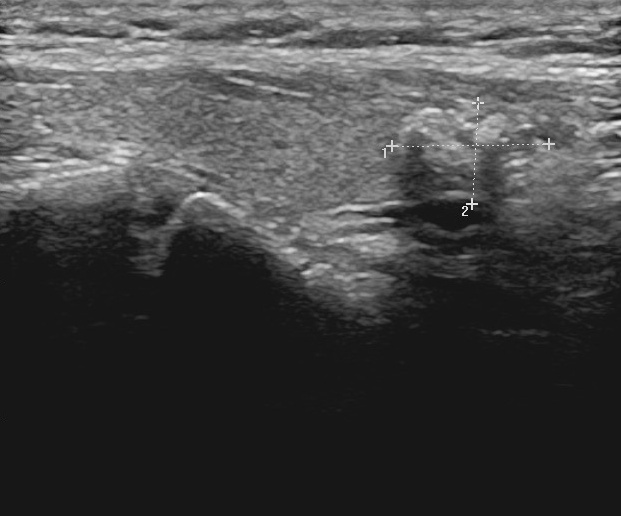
B-mode thyroid ultrasound.
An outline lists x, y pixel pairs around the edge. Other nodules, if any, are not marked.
{"nodules": [{"outline": [402, 106, 396, 118, 398, 137, 442, 190, 477, 208, 496, 210, 536, 185, 553, 153, 553, 137, 542, 122, 512, 104, 428, 101]}], "biopsy": "benign"}